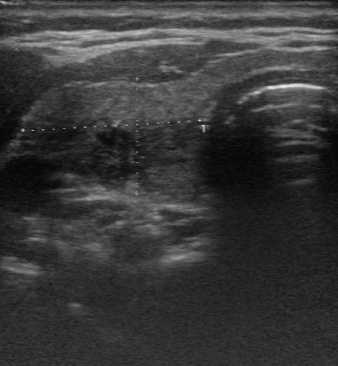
Thyroid sonogram, B-mode.
Calipers are visible.
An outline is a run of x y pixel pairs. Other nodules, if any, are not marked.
There is a thyroid nodule at 22 124 20 136 29 158 39 169 67 181 98 190 121 191 141 179 148 167 148 152 144 138 138 130 124 122 108 118 33 116. It spans about two fifths of the image width. Biopsy result: malignant.